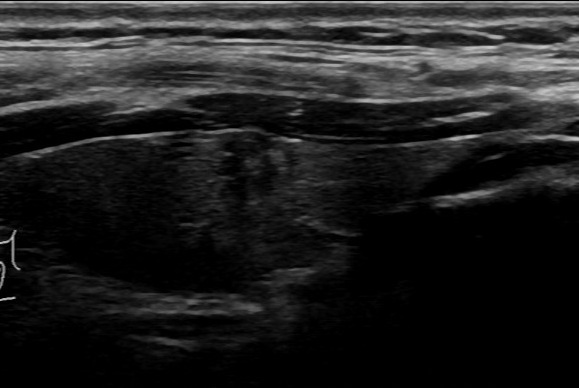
Still image from a thyroid ultrasound examination.
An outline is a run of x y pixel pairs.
Ultrasound: Thyroid nodule: 226 130 217 135 216 143 207 152 207 165 217 179 217 193 225 212 227 228 241 236 257 230 253 219 259 207 274 199 295 180 300 168 296 144 280 140 274 135 256 130.
Biopsy: malignant.